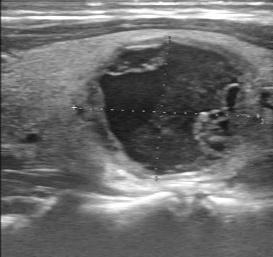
B-mode thyroid ultrasound.
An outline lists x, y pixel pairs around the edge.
Findings: The nodule is at [119, 40, 73, 99, 78, 122, 104, 161, 137, 180, 168, 181, 206, 175, 243, 151, 270, 105, 269, 79, 258, 63, 213, 40, 189, 33].
Cytology: benign.